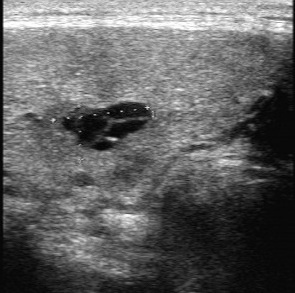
Neck ultrasound showing the thyroid, grey scale.
Calipers are visible.
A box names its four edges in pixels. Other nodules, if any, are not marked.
Nodule: left=36, top=96, right=150, bottom=162
Biopsy result: benign